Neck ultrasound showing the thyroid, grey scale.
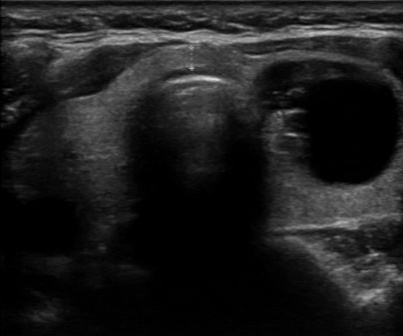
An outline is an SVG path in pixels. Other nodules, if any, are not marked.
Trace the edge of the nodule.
M257 69L251 93L262 118V146L267 155L309 170L317 182L344 189L376 182L392 165L400 147L403 112L396 88L384 72L369 65L331 58L279 57Z
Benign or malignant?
Cytology from needle biopsy was benign.